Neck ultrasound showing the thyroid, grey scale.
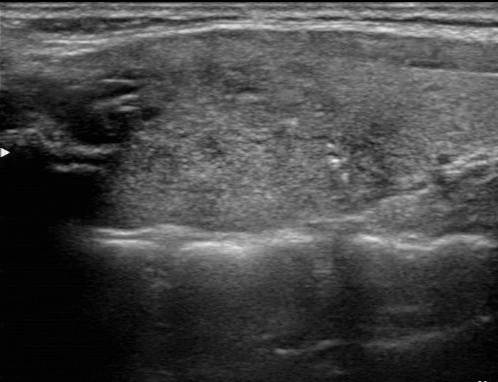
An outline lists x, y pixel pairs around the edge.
Findings: There is a thyroid nodule at [104, 186, 110, 212, 134, 227, 252, 231, 367, 208, 381, 200, 391, 167, 377, 127, 357, 112, 277, 89, 185, 91, 152, 107, 123, 141].
Cytology: malignant.